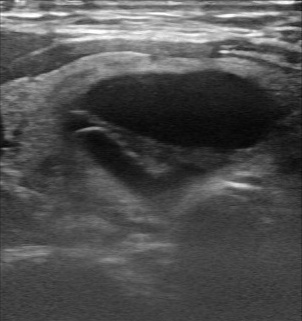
Grey-scale thyroid ultrasound image.
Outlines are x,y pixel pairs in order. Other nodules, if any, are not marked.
Biopsy-proven benign nodule at [7,155,16,183,49,199,125,220,165,221,211,198,254,195,298,170,302,102,280,70,258,58,113,56,76,69,38,92,15,118].